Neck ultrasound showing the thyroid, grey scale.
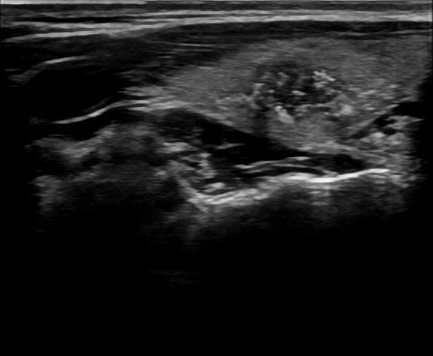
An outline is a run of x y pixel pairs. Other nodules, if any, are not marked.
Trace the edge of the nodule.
219 100 223 107 243 108 292 126 316 115 363 117 415 94 381 77 361 82 348 79 337 68 321 66 283 50 254 63 247 75 236 79
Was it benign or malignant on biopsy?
Cytology from needle biopsy was malignant.